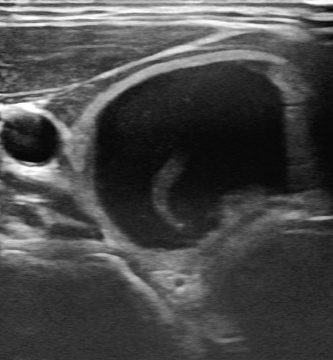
Neck ultrasound showing the thyroid, grey scale.
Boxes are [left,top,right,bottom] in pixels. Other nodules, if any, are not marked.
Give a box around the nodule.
[88,58,333,251]
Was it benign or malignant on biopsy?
Needle biopsy: benign.